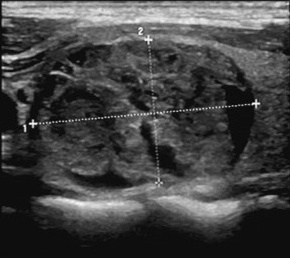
Grey-scale thyroid ultrasound image.
Calipers have been placed.
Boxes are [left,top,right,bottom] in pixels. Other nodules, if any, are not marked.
A focal thyroid nodule is seen at [28,32,257,189]. It was benign on biopsy.